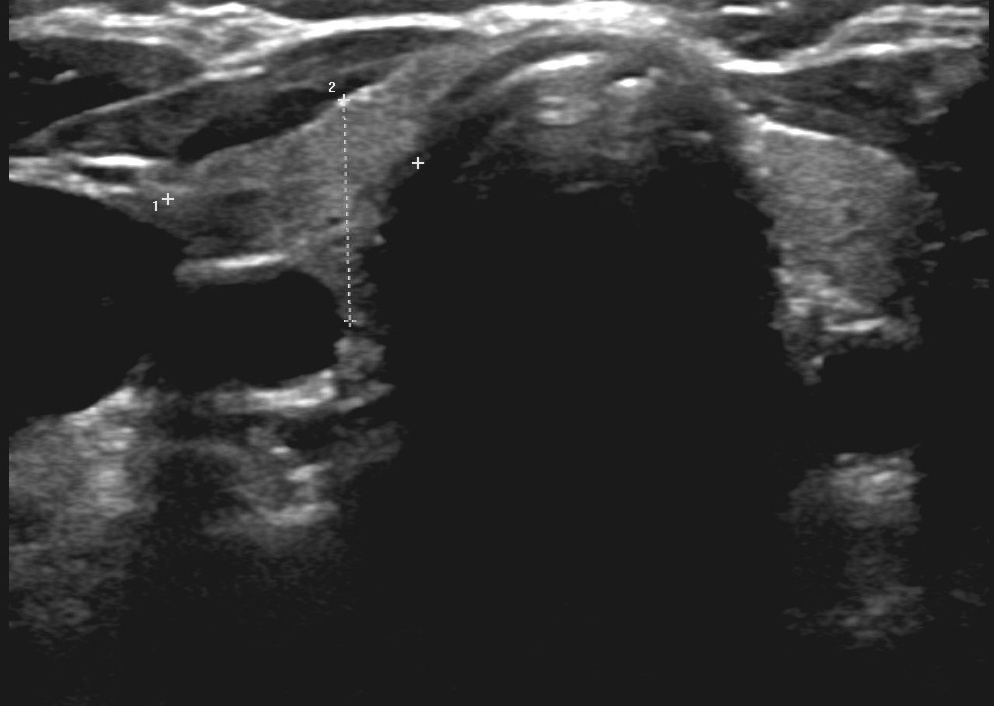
B-mode thyroid ultrasound.
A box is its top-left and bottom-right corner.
Location: (176, 173), (325, 258)
Cytology: benign